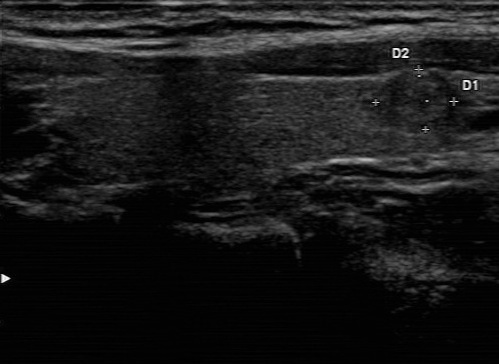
B-mode thyroid ultrasound.
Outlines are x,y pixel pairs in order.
There is a thyroid nodule at [382,86,377,103,388,115,403,126,423,131,437,130,446,127,455,115,457,102,452,86,444,78,432,72,417,71,402,74,389,80]. It was malignant on biopsy.